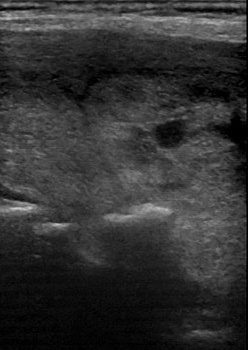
B-mode thyroid ultrasound.
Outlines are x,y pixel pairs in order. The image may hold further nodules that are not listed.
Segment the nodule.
[152,113,148,125,150,152,165,152,181,149,189,137,190,121,186,113]
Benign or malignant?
It was benign on biopsy.